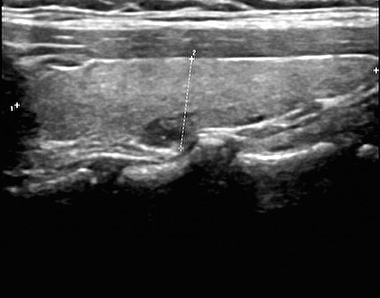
Thyroid sonogram, B-mode.
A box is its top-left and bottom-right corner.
Ultrasound: The nodule is at (139, 112), (196, 151).
Biopsy: benign.